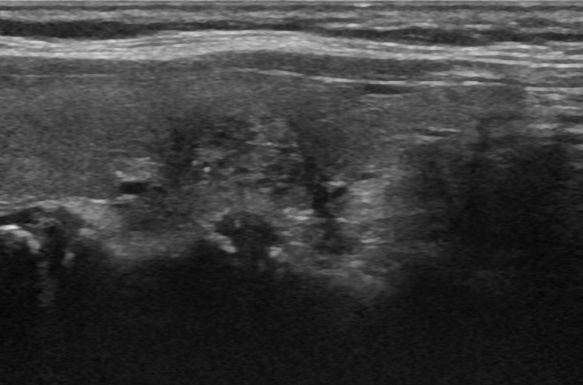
B-mode thyroid ultrasound.
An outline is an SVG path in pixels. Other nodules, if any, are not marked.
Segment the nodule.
M411 175L380 125L331 99L197 104L129 126L103 155L100 184L113 230L171 270L227 282L362 291L383 278Z
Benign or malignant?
Benign.